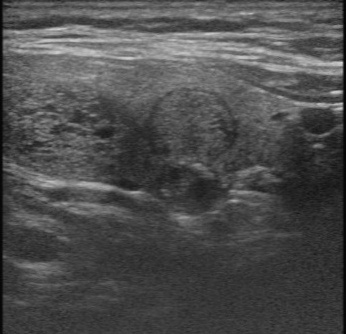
B-mode ultrasound of the thyroid.
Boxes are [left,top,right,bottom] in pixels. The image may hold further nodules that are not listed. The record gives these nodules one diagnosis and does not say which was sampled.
Finding: There are two marked nodules (left to right): [6,81,150,186]; [150,87,237,220].
Diagnosis on record: benign, recorded for the image as a whole.